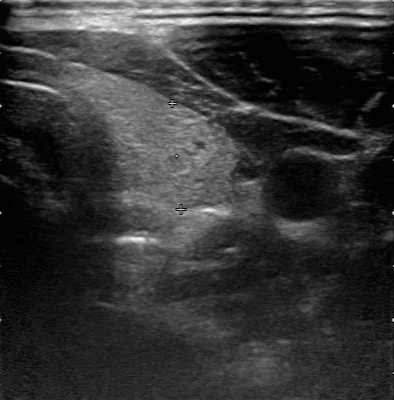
Still image from a thyroid ultrasound examination.
Calipers have been placed.
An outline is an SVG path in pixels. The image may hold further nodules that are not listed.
nodule: M164 104L131 126L125 133V142L140 190L153 201L180 210L203 199L224 180L231 161L229 139L217 122L185 105Z
biopsy: benign